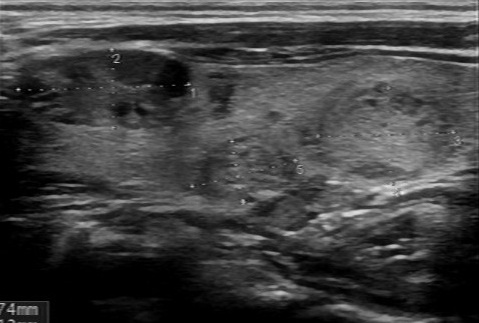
Thyroid sonogram, B-mode.
The image carries calipers.
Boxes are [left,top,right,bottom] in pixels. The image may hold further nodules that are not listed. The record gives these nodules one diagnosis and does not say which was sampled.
Three nodules are marked, from left to right: [7,47,243,139]; [187,132,300,209]; [292,79,474,185]. One diagnosis is recorded for this image: benign.